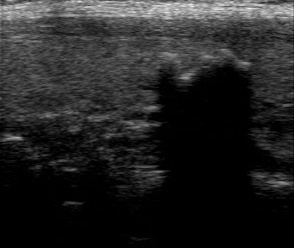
B-mode ultrasound of the thyroid.
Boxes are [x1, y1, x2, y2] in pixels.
The nodule is at [149, 45, 254, 110]. Benign on needle biopsy.